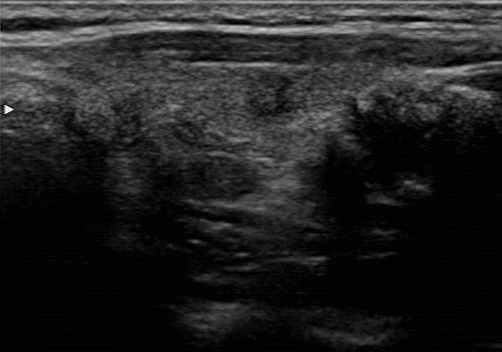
Still image from a thyroid ultrasound examination.
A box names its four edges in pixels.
Nodule: left=243, top=78, right=299, bottom=121
Biopsy result: malignant